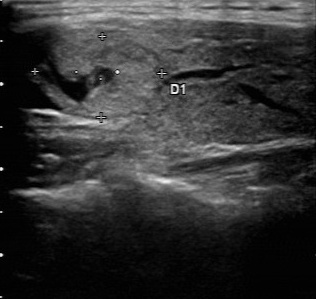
Grey-scale thyroid ultrasound image.
The image carries calipers.
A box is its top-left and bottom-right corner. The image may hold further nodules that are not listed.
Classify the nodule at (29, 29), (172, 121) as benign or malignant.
Needle biopsy: malignant.